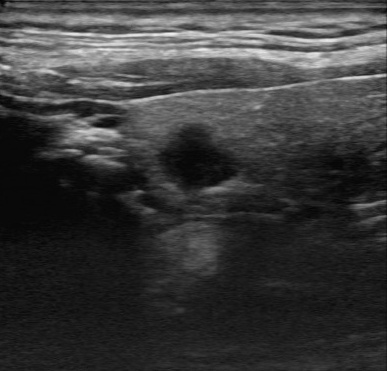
B-mode ultrasound of the thyroid.
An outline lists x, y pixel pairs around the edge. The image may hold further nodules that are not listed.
{"nodules": [{"outline": [162, 142, 159, 158, 163, 174, 176, 184, 183, 187, 214, 186, 233, 178, 238, 165, 220, 133, 213, 126, 204, 124, 188, 125, 174, 131]}], "biopsy": "benign"}